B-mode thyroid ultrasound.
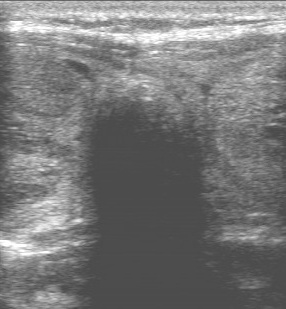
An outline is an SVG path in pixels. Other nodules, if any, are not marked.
Location: M103 90L92 120L91 135L95 144L125 152L157 153L180 149L195 138L197 124L194 107L189 94L179 83L150 72H131L114 79Z
Cytology: benign